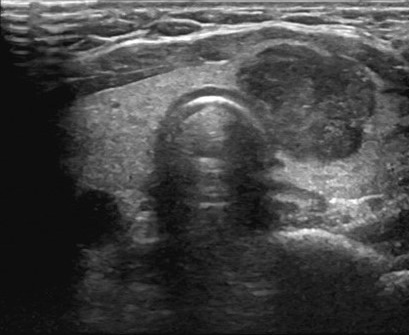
B-mode ultrasound of the thyroid.
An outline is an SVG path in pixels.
A nodule is marked at M236 65V89L262 122L271 150L309 163L339 162L357 153L364 141L366 126L378 111L374 78L364 63L341 52L325 53L298 41H283L249 54Z. Cytology from needle biopsy was malignant.